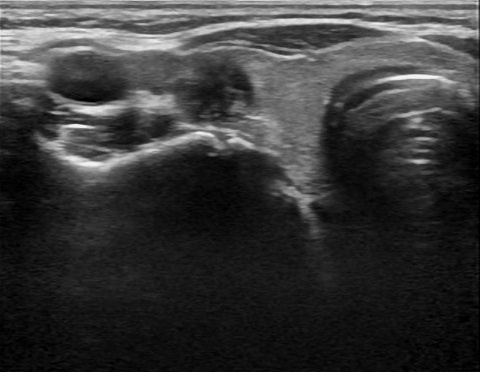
B-mode thyroid ultrasound.
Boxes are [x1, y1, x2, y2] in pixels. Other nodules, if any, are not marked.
{"nodules": [{"box": [174, 51, 257, 126]}], "biopsy": "malignant"}